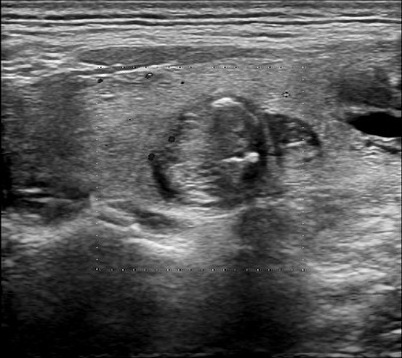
Thyroid ultrasound.
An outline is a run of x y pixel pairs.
A focal thyroid nodule is seen at 150 155 156 189 170 203 212 210 272 202 316 181 324 164 320 138 309 122 263 111 224 93 204 93 182 104. It spans about two fifths of the image width. Benign on needle biopsy.